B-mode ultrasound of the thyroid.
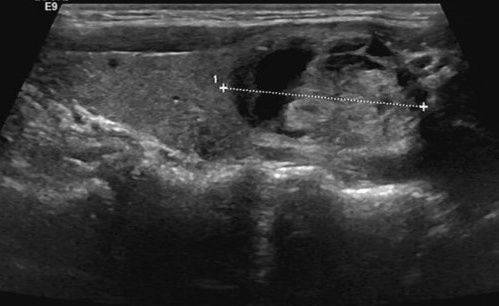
The image carries calipers.
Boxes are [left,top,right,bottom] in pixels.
Thyroid nodule: [226,29,432,149]. Benign on needle biopsy.